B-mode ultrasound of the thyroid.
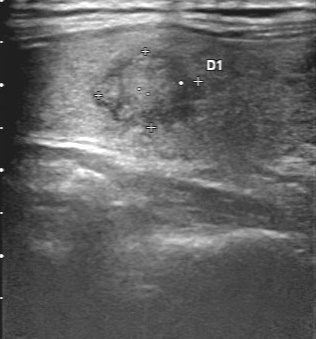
Calipers are visible.
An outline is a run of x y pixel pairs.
Location: 90 91 94 107 105 116 139 128 195 129 206 118 210 109 209 93 191 76 185 60 178 54 162 49 139 50 114 60 104 69
Cytology: malignant